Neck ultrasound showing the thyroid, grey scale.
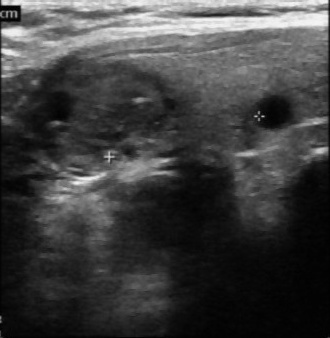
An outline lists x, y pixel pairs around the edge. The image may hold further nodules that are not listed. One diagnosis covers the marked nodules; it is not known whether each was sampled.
{"nodules": [{"outline": [71, 55, 57, 62, 41, 80, 30, 115, 36, 135, 52, 161, 70, 174, 86, 177, 122, 164, 147, 145, 159, 129, 167, 97, 165, 87, 143, 72, 121, 64, 101, 65]}, {"outline": [253, 106, 252, 114, 258, 123, 266, 128, 279, 128, 287, 125, 292, 120, 294, 113, 290, 102, 281, 96, 267, 96, 261, 98]}], "recorded_diagnosis": "benign"}